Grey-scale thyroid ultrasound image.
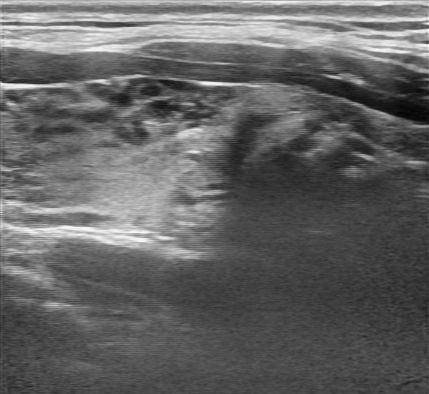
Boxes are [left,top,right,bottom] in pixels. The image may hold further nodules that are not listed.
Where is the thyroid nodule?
[107,78,221,145]
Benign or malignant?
Biopsy result: benign.